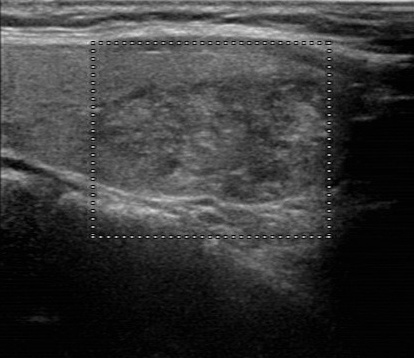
Thyroid ultrasound.
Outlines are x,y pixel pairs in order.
Nodule: [317,90,292,80,228,79,115,95,95,106,82,128,81,173,125,197,171,206,282,206,311,189,323,161,324,123]
Biopsy result: benign